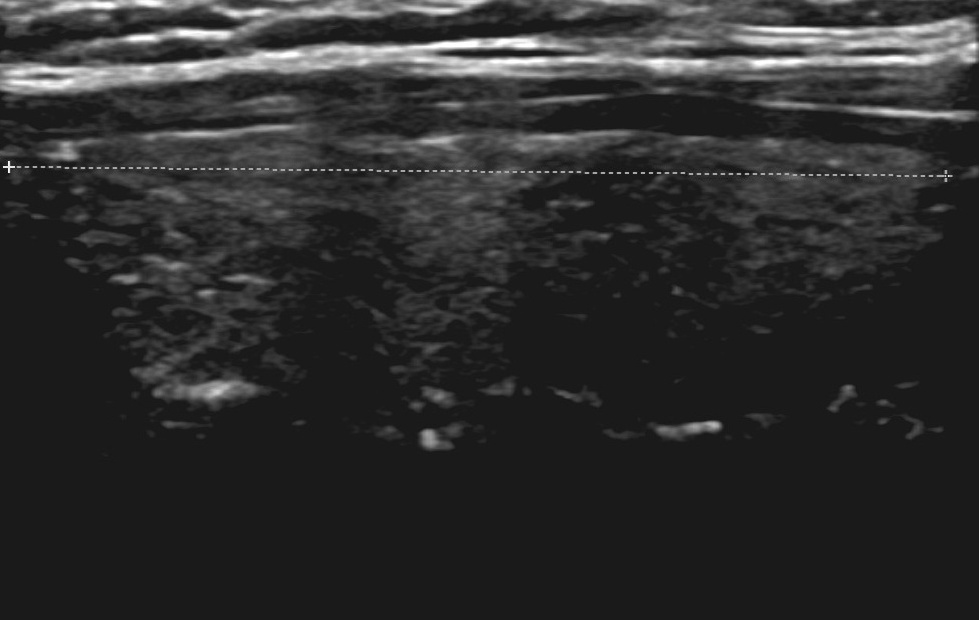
Thyroid sonogram, B-mode.
Calipers have been placed.
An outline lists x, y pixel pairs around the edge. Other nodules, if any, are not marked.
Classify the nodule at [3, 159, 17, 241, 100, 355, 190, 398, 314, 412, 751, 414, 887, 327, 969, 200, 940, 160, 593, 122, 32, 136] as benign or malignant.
Malignant.